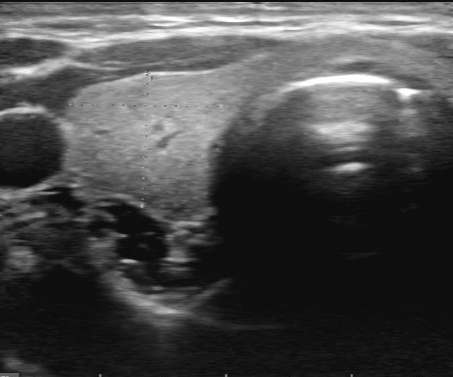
Grey-scale thyroid ultrasound image.
Calipers have been placed.
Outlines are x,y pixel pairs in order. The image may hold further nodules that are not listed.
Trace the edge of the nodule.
[155,73,106,87,98,101,92,128,93,155,98,161,112,167,129,168,188,136,191,130,186,119,177,110,166,87]
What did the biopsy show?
Malignant.